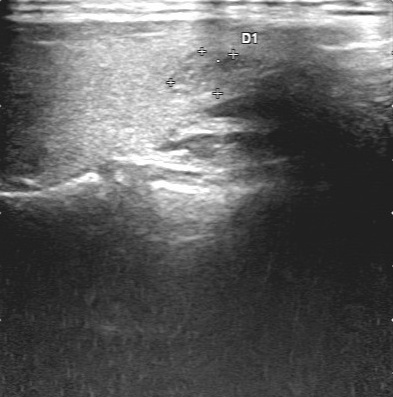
B-mode thyroid ultrasound.
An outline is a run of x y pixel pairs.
Biopsy-proven benign nodule at 232 48 223 44 210 44 191 48 180 55 171 66 169 82 174 92 184 101 219 101 228 97 238 88 241 76 241 57.